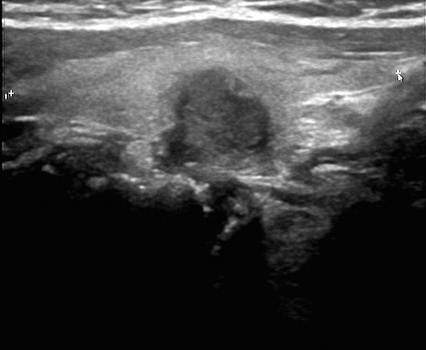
Grey-scale thyroid ultrasound image.
Calipers have been placed.
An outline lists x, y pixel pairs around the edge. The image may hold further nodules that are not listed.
nodule: [248, 82, 237, 74, 221, 69, 186, 73, 171, 82, 160, 98, 154, 121, 152, 155, 158, 167, 165, 173, 196, 181, 229, 177, 260, 167, 270, 150, 271, 123, 262, 98]
biopsy: malignant